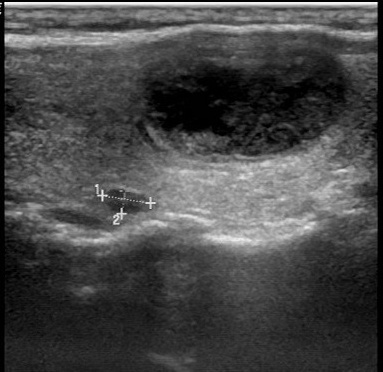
Grey-scale thyroid ultrasound image.
Calipers have been placed.
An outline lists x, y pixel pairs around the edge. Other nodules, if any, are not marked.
Location: [348, 79, 319, 52, 193, 56, 158, 63, 140, 81, 140, 132, 156, 152, 222, 163, 315, 149, 336, 121]
Cytology: benign